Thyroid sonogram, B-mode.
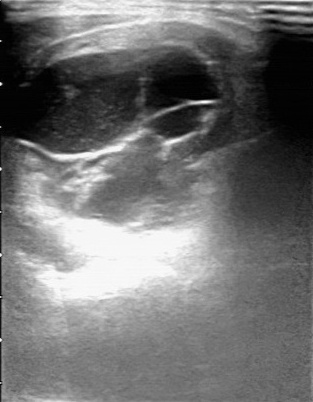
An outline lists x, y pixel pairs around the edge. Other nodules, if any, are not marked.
{"nodules": [{"outline": [241, 44, 227, 34, 177, 35, 4, 68, 6, 160, 26, 196, 92, 224, 136, 232, 188, 230, 202, 218, 248, 114, 250, 86]}], "biopsy": "benign"}